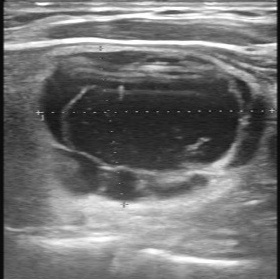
B-mode ultrasound of the thyroid.
Calipers are visible.
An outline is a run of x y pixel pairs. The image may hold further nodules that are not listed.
Biopsy-proven benign nodule at 37 92 38 112 66 188 118 203 178 205 252 161 270 118 269 97 243 73 162 48 72 48 57 60.